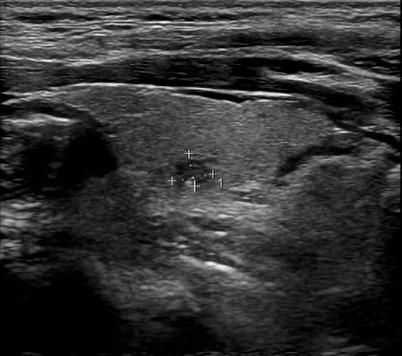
Still image from a thyroid ultrasound examination.
Calipers have been placed.
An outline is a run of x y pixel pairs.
A small thyroid nodule at 212 161 202 155 189 155 175 160 168 169 168 180 170 186 175 192 181 194 199 192 204 190 209 186 213 178, recorded as benign. It spans about a tenth of the image width.